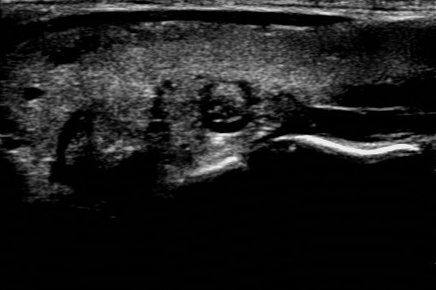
Still image from a thyroid ultrasound examination.
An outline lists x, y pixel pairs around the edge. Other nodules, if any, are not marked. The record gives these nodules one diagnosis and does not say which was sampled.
{"nodules": [{"outline": [176, 101, 164, 95, 105, 95, 83, 105, 67, 116, 57, 135, 51, 180, 59, 184, 77, 181, 115, 182, 145, 178, 170, 168, 170, 149, 184, 122]}, {"outline": [245, 82, 237, 78, 226, 79, 209, 84, 196, 91, 189, 104, 203, 133, 237, 134, 248, 125, 253, 112, 254, 97, 252, 89]}], "recorded_diagnosis": "benign"}